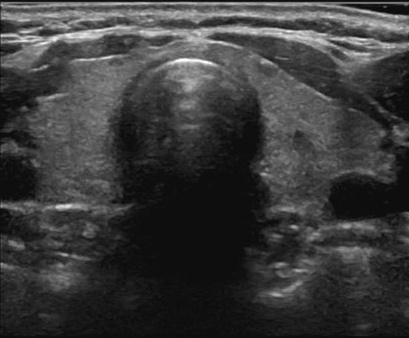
Still image from a thyroid ultrasound examination.
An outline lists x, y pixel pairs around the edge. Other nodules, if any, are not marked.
{"nodules": [{"outline": [298, 126, 288, 133, 288, 146, 290, 150, 299, 156, 308, 156, 313, 147, 313, 144, 309, 135]}], "recorded_diagnosis": "benign"}